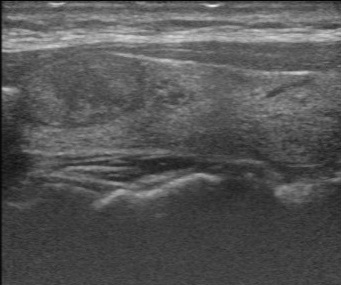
Thyroid sonogram, B-mode.
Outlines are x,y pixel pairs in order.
Findings: The nodule is at [18,105,25,119,54,128,96,127,138,107,150,96,151,80,146,69,137,60,122,55,58,55,41,62,23,77].
Cytology: benign.